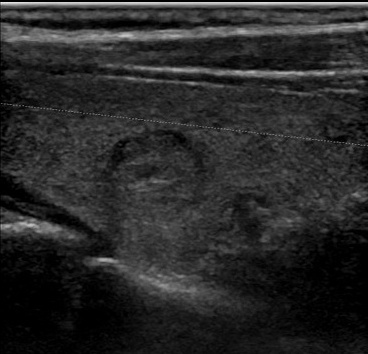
Grey-scale thyroid ultrasound image.
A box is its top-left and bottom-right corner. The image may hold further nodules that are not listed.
The nodule is at (112, 133), (202, 201). Its width is about a quarter of the image's. Biopsy result: benign.